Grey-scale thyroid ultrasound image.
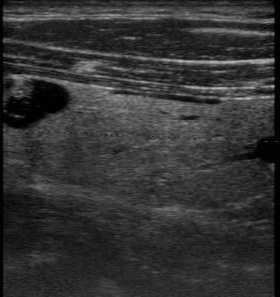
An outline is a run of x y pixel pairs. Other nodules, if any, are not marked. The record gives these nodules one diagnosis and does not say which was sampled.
Two areas are marked as nodules, from left to right: 4 77 2 111 3 127 30 129 44 119 56 116 70 109 73 94 61 83 39 78; 275 134 258 135 252 141 244 142 235 146 223 158 230 162 247 161 258 158 260 160 261 165 276 165 (lobed; may hold touching nodules). One diagnosis is recorded for this image: benign.